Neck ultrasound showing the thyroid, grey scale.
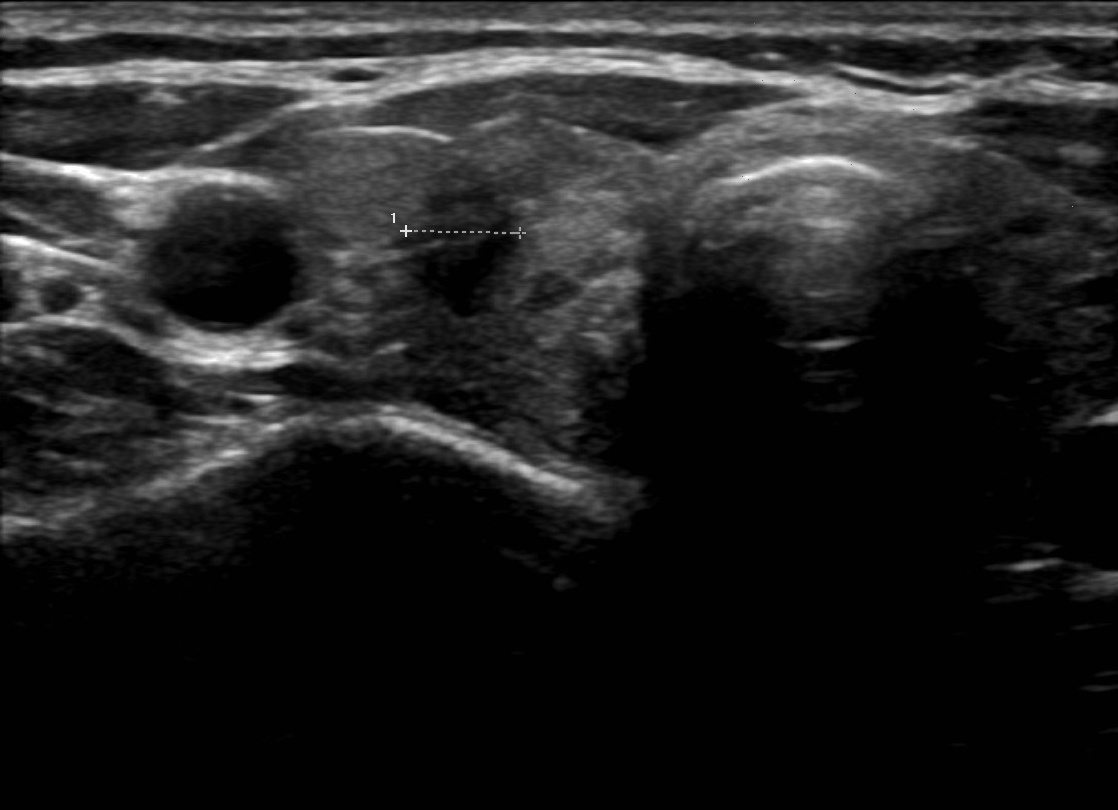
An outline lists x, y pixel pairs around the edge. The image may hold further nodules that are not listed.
Biopsy-proven malignant nodule at [455, 156, 432, 165, 417, 182, 412, 210, 397, 234, 400, 258, 420, 286, 442, 306, 472, 319, 491, 310, 495, 289, 523, 237, 517, 219, 477, 164].